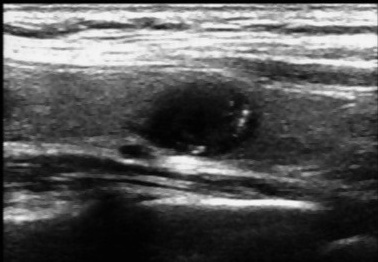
Grey-scale thyroid ultrasound image.
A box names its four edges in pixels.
Location: left=134, top=83, right=258, bottom=161
Cytology: benign